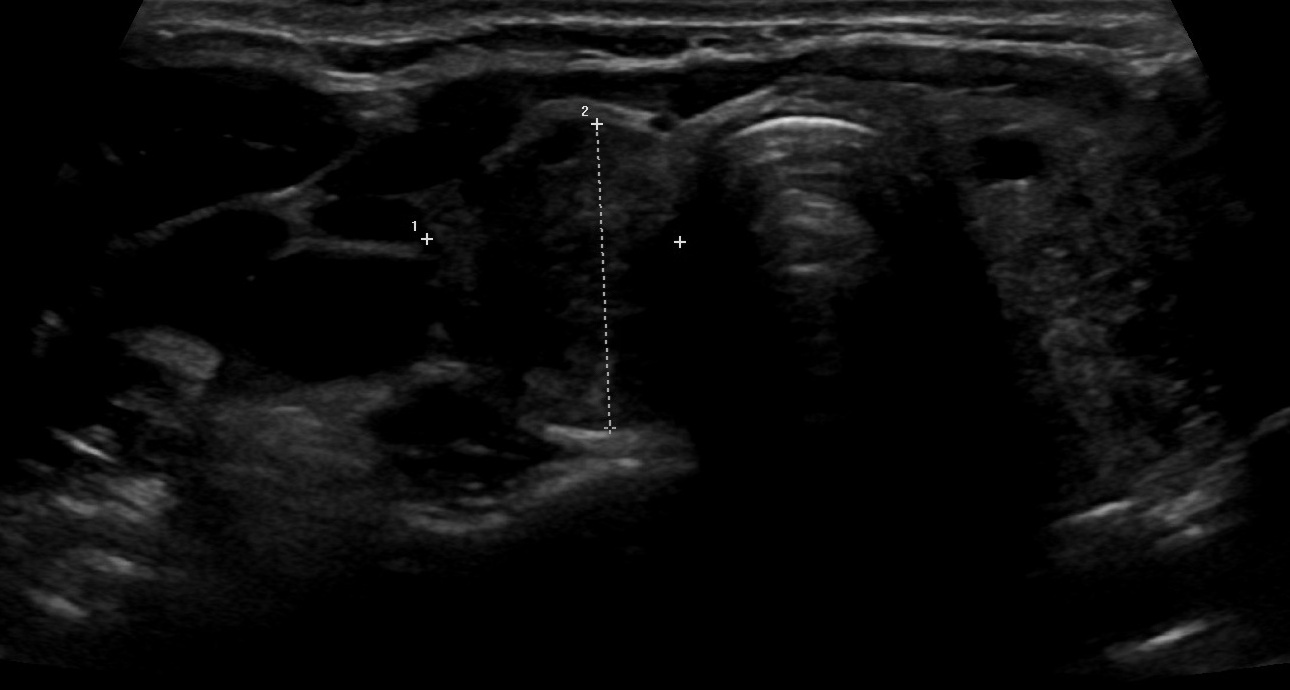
B-mode ultrasound of the thyroid.
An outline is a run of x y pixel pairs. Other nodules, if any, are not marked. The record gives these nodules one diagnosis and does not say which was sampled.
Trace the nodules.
There are two marked nodules (left to right): 471 144 446 167 426 224 430 304 460 365 486 393 543 422 635 430 653 420 680 384 694 279 694 207 677 155 664 138 605 118 520 127; 967 136 965 148 967 166 980 179 1021 179 1040 173 1055 164 1057 148 1051 136 1026 126 1000 121 980 126.
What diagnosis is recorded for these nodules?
The diagnosis recorded for this image is benign.